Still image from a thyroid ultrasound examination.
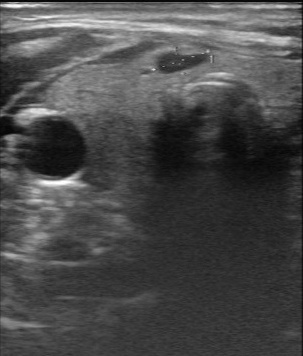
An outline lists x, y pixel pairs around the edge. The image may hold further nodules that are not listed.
{"nodules": [{"outline": [153, 65, 158, 72, 171, 75, 185, 71, 199, 69, 217, 56, 209, 52, 182, 53, 177, 50, 165, 49, 153, 56]}], "biopsy": "malignant"}